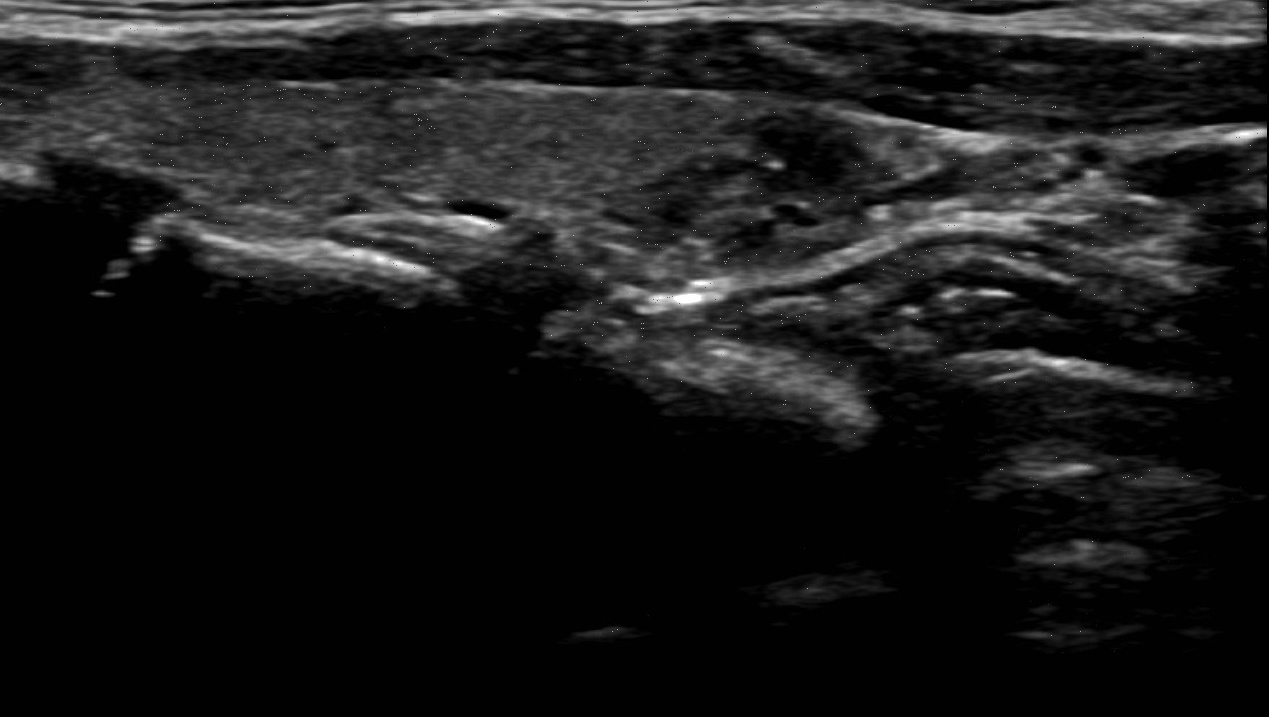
Thyroid sonogram, B-mode.
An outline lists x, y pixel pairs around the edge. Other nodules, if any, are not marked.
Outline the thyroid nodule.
[964, 169, 941, 126, 799, 100, 715, 121, 723, 136, 745, 141, 709, 146, 578, 195, 595, 218, 618, 224, 594, 232, 664, 270, 783, 277, 922, 220, 960, 190]
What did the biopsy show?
Needle biopsy: malignant.